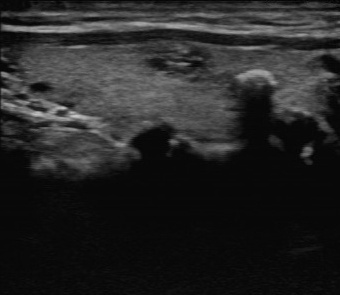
B-mode ultrasound of the thyroid.
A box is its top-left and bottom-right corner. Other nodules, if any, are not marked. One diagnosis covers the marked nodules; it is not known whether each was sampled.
Nodule 1: (161, 44), (214, 81)
Nodule 2: (232, 62), (279, 99)
Recorded diagnosis: benign (for the image as a whole)